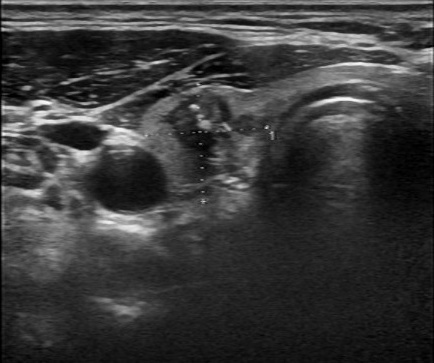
Neck ultrasound showing the thyroid, grey scale.
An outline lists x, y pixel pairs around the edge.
Ultrasound: A focal thyroid nodule is seen at [177, 98, 165, 114, 164, 128, 177, 143, 187, 164, 189, 176, 195, 185, 231, 186, 255, 173, 261, 164, 264, 148, 261, 130, 248, 109, 217, 90, 194, 91]. Its width is about a quarter of the image's.
Biopsy: malignant.